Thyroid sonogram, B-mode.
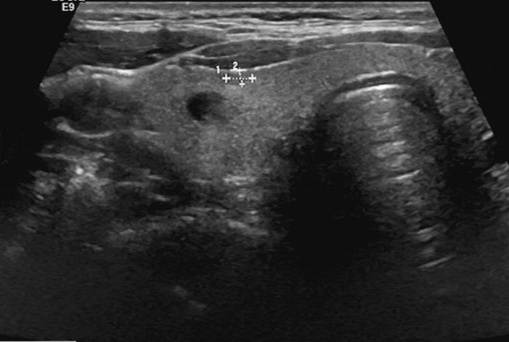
Calipers are visible.
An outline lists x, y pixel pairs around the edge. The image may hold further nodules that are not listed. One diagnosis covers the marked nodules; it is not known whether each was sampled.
There are two marked nodules (left to right): [182, 100, 182, 108, 186, 116, 201, 123, 215, 123, 226, 121, 234, 113, 234, 104, 231, 97, 217, 90, 200, 89, 191, 93]; [255, 77, 250, 73, 239, 72, 226, 75, 224, 82, 230, 85, 246, 85, 253, 83]. The diagnosis recorded for this image is benign.